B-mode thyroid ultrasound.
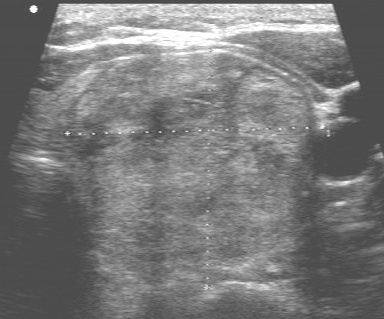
Calipers are visible.
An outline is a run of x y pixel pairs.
Findings: A focal thyroid nodule is seen at 104 75 83 98 69 132 69 166 99 275 139 294 186 298 250 291 289 276 306 241 312 202 312 134 306 106 292 88 240 56 215 50 153 50.
Cytology: benign.